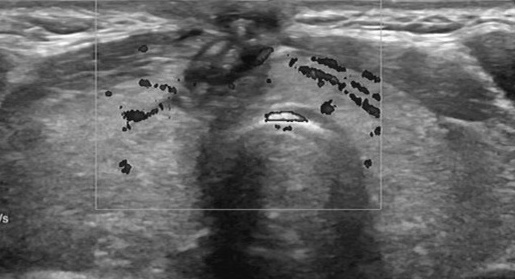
Still image from a thyroid ultrasound examination.
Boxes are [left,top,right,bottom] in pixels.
Nodule: [180,42,266,117]
Biopsy result: benign